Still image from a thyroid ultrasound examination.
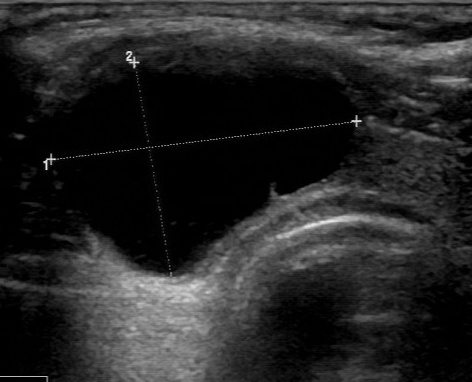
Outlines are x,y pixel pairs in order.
Benign nodule (needle biopsy): [336,58,299,45,234,39,134,40,104,51,45,117,45,177,68,223,125,265,157,275,184,272,239,223,338,177,355,160,359,98].